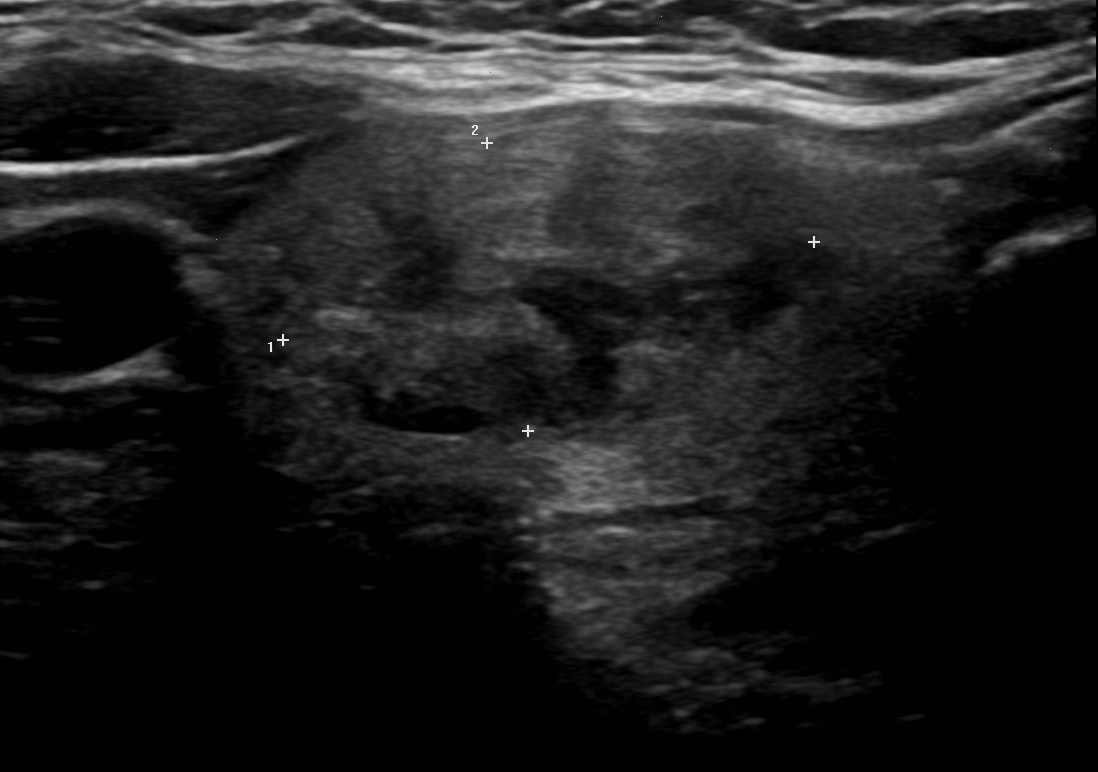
Thyroid sonogram, B-mode.
Calipers have been placed.
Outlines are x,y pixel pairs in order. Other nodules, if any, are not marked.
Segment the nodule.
[820,213,788,147,756,133,626,120,404,129,281,167,249,225,247,291,272,350,416,437,682,430,781,364,813,294]
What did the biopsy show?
Malignant.